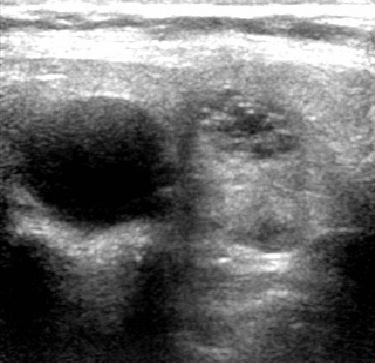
Thyroid sonogram, B-mode.
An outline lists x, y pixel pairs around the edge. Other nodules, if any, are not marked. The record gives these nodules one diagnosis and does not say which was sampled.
Two nodules are marked, from left to right: [167, 122, 149, 104, 122, 89, 85, 92, 51, 102, 29, 125, 14, 154, 24, 208, 44, 226, 74, 232, 133, 230, 163, 220, 180, 207, 187, 188]; [204, 89, 192, 104, 187, 132, 197, 214, 219, 230, 248, 241, 288, 245, 304, 226, 313, 198, 317, 166, 305, 125, 278, 93, 255, 84, 221, 84]. One diagnosis is recorded for this image: benign.